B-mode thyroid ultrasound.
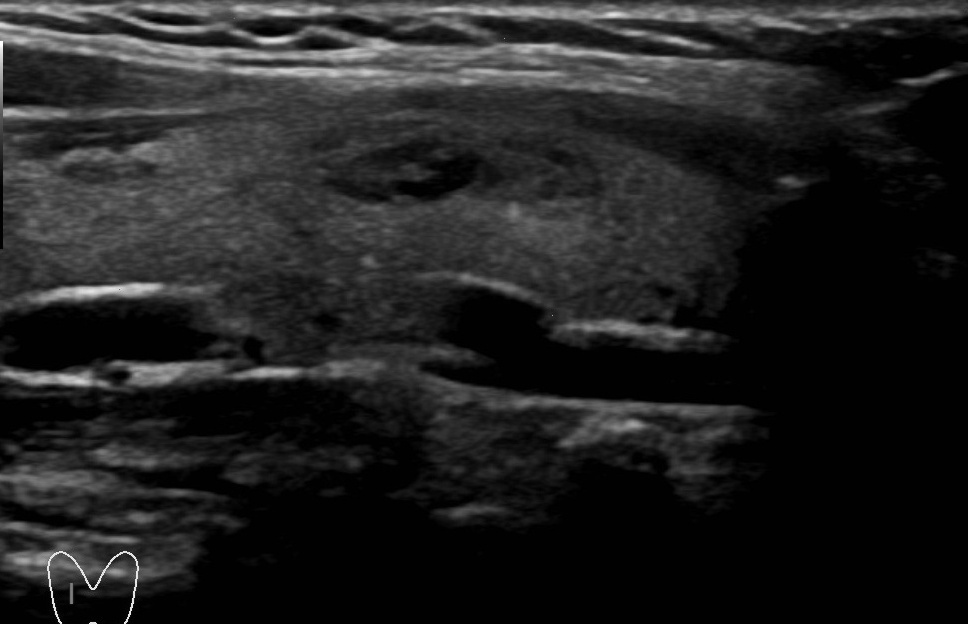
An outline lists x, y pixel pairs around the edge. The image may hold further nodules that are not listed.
Finding: There is a thyroid nodule at [323, 164, 323, 183, 334, 192, 390, 208, 499, 199, 528, 202, 570, 197, 586, 188, 586, 168, 567, 154, 484, 134, 361, 139, 334, 150]. Its width is about a quarter of the image's.
Biopsy outcome: benign.